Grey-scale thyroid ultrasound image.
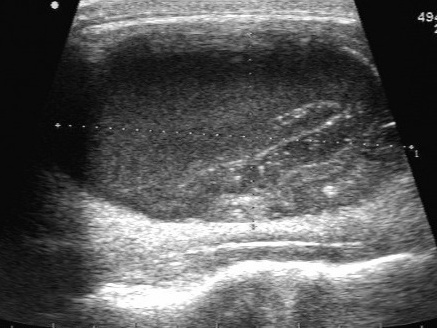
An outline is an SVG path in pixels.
A focal thyroid nodule is seen at M40 103L41 176L68 195L153 226L304 224L384 198L406 181L418 156L398 73L357 24L142 19L71 34Z. Needle biopsy: benign.